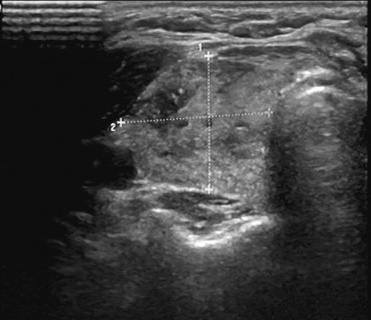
B-mode thyroid ultrasound.
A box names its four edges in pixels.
Location: left=119, top=55, right=272, bottom=198
Cytology: benign